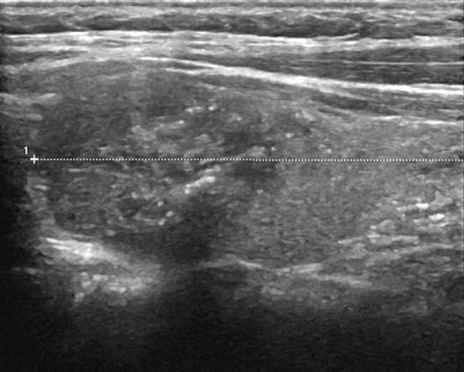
Still image from a thyroid ultrasound examination.
Calipers are visible.
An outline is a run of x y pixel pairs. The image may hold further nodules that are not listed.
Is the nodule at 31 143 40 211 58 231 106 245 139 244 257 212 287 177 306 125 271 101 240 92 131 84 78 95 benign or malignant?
Biopsy result: malignant.